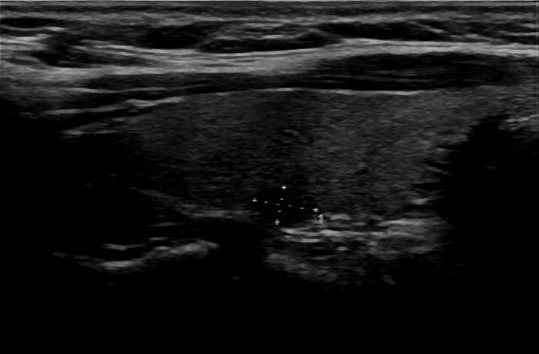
B-mode ultrasound of the thyroid.
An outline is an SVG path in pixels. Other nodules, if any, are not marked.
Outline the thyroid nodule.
M253 188L250 200L262 214L288 227L309 222L316 211L314 200L306 191L290 183L268 184Z
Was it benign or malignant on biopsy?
Malignant.